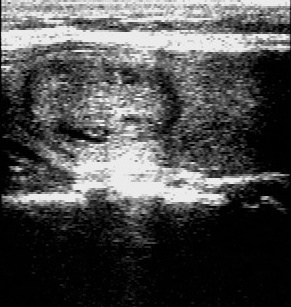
Thyroid sonogram, B-mode.
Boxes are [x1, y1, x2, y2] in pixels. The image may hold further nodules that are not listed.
{"nodules": [{"box": [20, 57, 184, 154]}], "biopsy": "benign"}